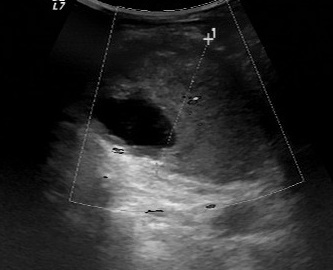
Still image from a thyroid ultrasound examination.
Calipers are visible.
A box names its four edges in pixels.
Thyroid nodule: left=79, top=29, right=279, bottom=189. Cytology from needle biopsy was benign.